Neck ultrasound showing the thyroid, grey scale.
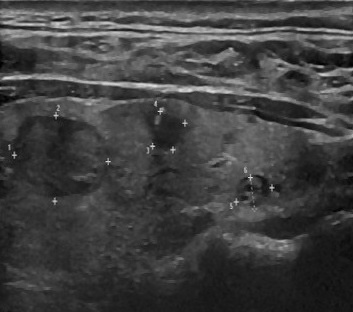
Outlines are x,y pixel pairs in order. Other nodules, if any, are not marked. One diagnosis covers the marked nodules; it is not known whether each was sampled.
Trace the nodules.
Three nodules are marked, from left to right: [15,132,11,152,12,168,17,182,29,191,42,195,60,195,90,190,101,182,107,169,107,149,98,128,90,122,67,116,35,117,23,123]; [154,112,150,116,151,141,156,148,163,150,175,149,186,134,187,122,183,114]; [241,181,236,193,237,201,246,207,257,208,263,206,268,200,267,187,263,180,260,177,249,177].
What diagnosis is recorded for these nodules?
The diagnosis recorded for this image is benign.